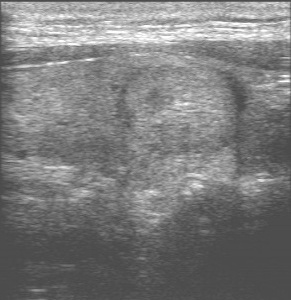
Still image from a thyroid ultrasound examination.
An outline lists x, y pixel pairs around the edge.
A focal thyroid nodule is seen at [130, 75, 124, 91, 126, 128, 147, 149, 198, 149, 224, 141, 232, 125, 234, 106, 221, 73, 206, 65, 187, 60, 144, 62]. Cytology from needle biopsy was benign.